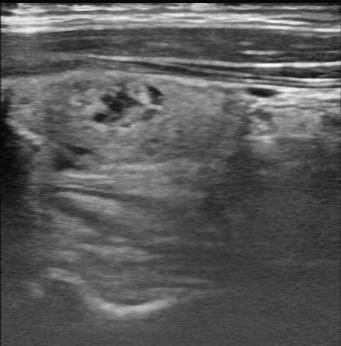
B-mode thyroid ultrasound.
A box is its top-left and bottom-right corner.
Thyroid nodule: (42, 77), (166, 134). Cytology from needle biopsy was benign.